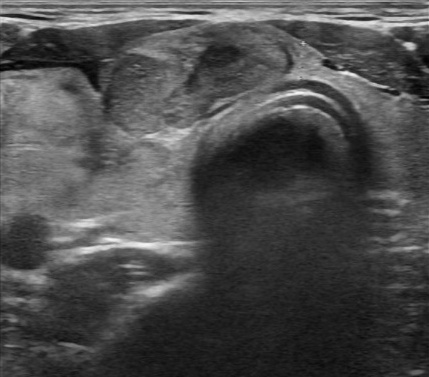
B-mode ultrasound of the thyroid.
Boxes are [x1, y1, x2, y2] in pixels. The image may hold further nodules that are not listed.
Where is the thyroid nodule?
[102, 22, 289, 136]
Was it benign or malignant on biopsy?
Benign.